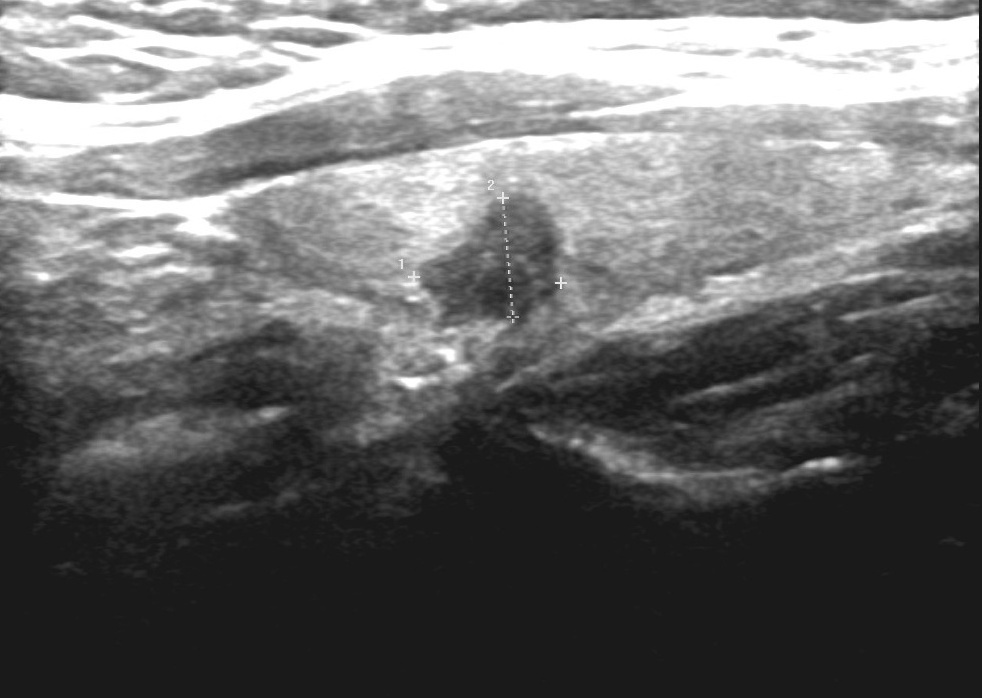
B-mode ultrasound of the thyroid.
The image carries calipers.
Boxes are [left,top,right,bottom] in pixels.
The nodule is at [415,199,568,326]. Cytology from needle biopsy was malignant.